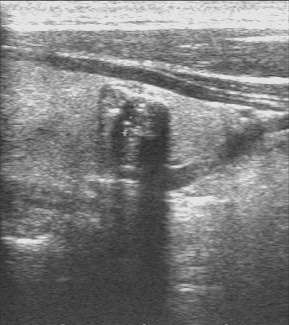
B-mode ultrasound of the thyroid.
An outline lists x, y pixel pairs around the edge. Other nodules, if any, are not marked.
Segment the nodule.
[98, 89, 91, 103, 89, 118, 90, 128, 98, 138, 123, 146, 152, 148, 167, 140, 173, 132, 174, 107, 165, 95, 149, 90, 135, 82, 118, 78]
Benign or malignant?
Biopsy result: malignant.